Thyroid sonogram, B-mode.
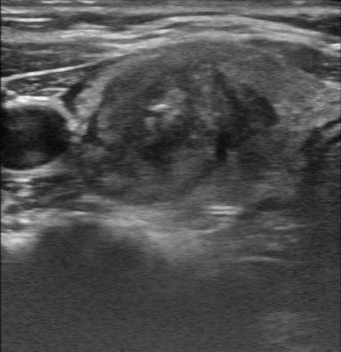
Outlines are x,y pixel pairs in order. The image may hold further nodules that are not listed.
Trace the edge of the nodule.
[341,56,288,38,148,47,104,81,84,132,63,129,65,145,56,158,88,196,179,213,218,204,240,209,238,217,249,220,283,213,306,222,328,184,331,151,341,150]
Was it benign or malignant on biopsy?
Cytology from needle biopsy was malignant.